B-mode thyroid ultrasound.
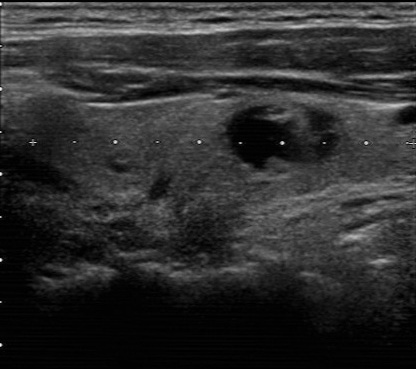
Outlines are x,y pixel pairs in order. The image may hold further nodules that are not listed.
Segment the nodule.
[224,125,227,144,237,157,253,165,273,170,302,168,328,158,341,146,344,131,340,118,311,106,294,103,257,104,235,114]
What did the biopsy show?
Needle biopsy: benign.